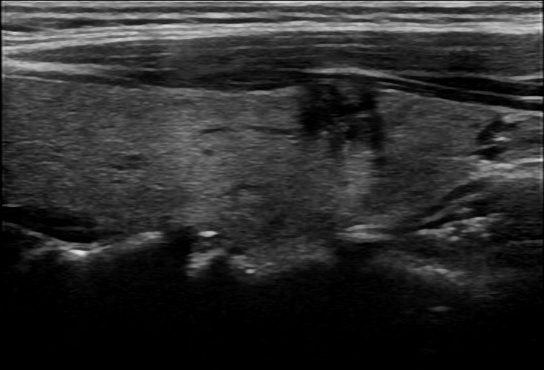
Neck ultrasound showing the thyroid, grey scale.
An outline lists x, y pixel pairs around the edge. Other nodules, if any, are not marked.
{"nodules": [{"outline": [297, 91, 295, 112, 299, 122, 301, 139, 309, 151, 320, 158, 344, 163, 367, 164, 382, 156, 389, 131, 385, 106, 375, 87, 343, 79, 320, 79, 310, 81]}], "biopsy": "malignant"}